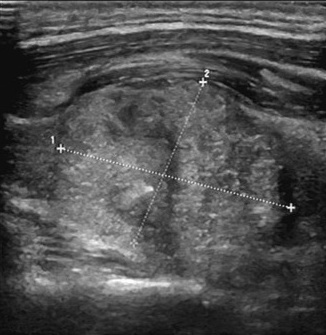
Neck ultrasound showing the thyroid, grey scale.
Calipers have been placed.
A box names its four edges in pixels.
The nodule is at left=47, top=75, right=300, bottom=281. It spans about three quarters of the image width. Cytology from needle biopsy was malignant.